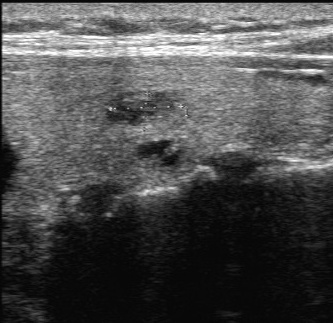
Thyroid sonogram, B-mode.
Calipers are visible.
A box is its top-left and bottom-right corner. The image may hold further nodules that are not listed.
A nodule is marked at (105, 91), (184, 129). It spans about a quarter of the image width. Benign on needle biopsy.